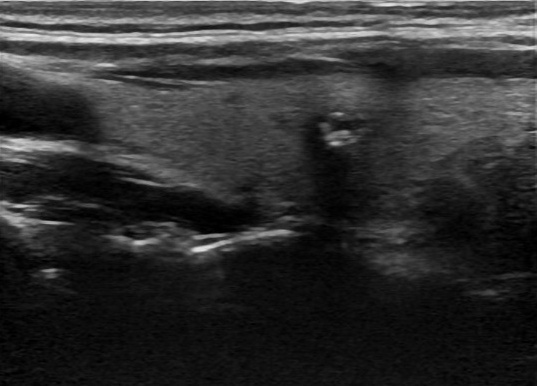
B-mode thyroid ultrasound.
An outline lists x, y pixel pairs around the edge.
A nodule is marked at [367, 117, 364, 112, 358, 109, 340, 105, 332, 108, 315, 109, 311, 111, 306, 119, 305, 127, 311, 137, 316, 141, 334, 146, 356, 144, 365, 139, 369, 127]. Its width is about an eighth of the image's. Recorded diagnosis: malignant.